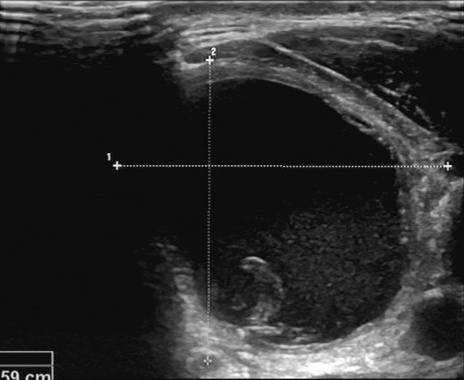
B-mode ultrasound of the thyroid.
The image carries calipers.
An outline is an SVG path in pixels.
The nodule is at M174 86L131 125L115 166L138 241L186 311L221 338L263 350L336 346L384 315L415 273L434 226L427 190L403 155L355 109L297 79L246 71Z. Needle biopsy: benign.